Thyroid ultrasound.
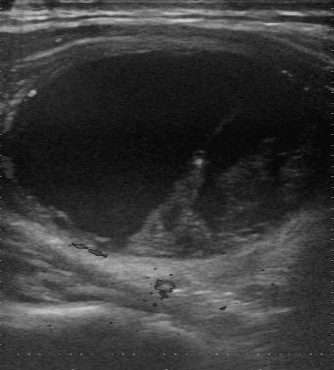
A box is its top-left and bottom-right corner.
Finding: There is a thyroid nodule at (0, 49), (331, 258).
Biopsy outcome: benign.